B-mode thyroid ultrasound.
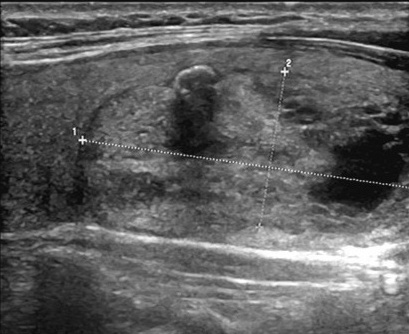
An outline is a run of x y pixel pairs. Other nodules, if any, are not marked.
Finding: A focal thyroid nodule is seen at 77 141 87 206 103 222 137 232 344 231 380 214 409 175 409 121 394 97 299 67 151 76 114 90.
Biopsy outcome: benign.